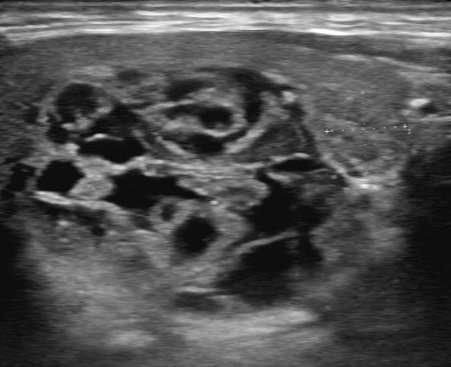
Grey-scale thyroid ultrasound image.
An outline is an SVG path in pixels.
A focal thyroid nodule is seen at M0 200L10 224L81 280L201 322L243 323L356 268L376 196L400 183L426 136L451 131V90L253 60L131 56L63 67L5 108Z. Biopsy result: benign.